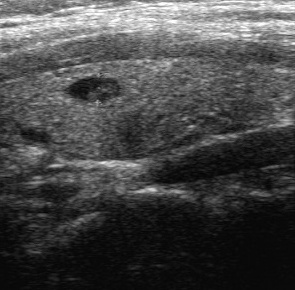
Neck ultrasound showing the thyroid, grey scale.
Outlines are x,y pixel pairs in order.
Findings: Thyroid nodule: [60,92,61,94,71,100,91,106,106,105,112,99,119,96,123,88,121,81,117,76,101,73,88,73,62,85].
Cytology: malignant.